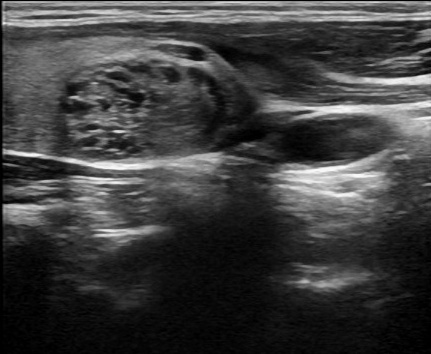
B-mode thyroid ultrasound.
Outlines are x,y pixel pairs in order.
A focal thyroid nodule is seen at [229,85,212,69,153,55,77,68,64,80,60,93,67,145,72,155,98,162,199,155,221,134,229,110]. Its width is about two fifths of the image's. Biopsy result: benign.